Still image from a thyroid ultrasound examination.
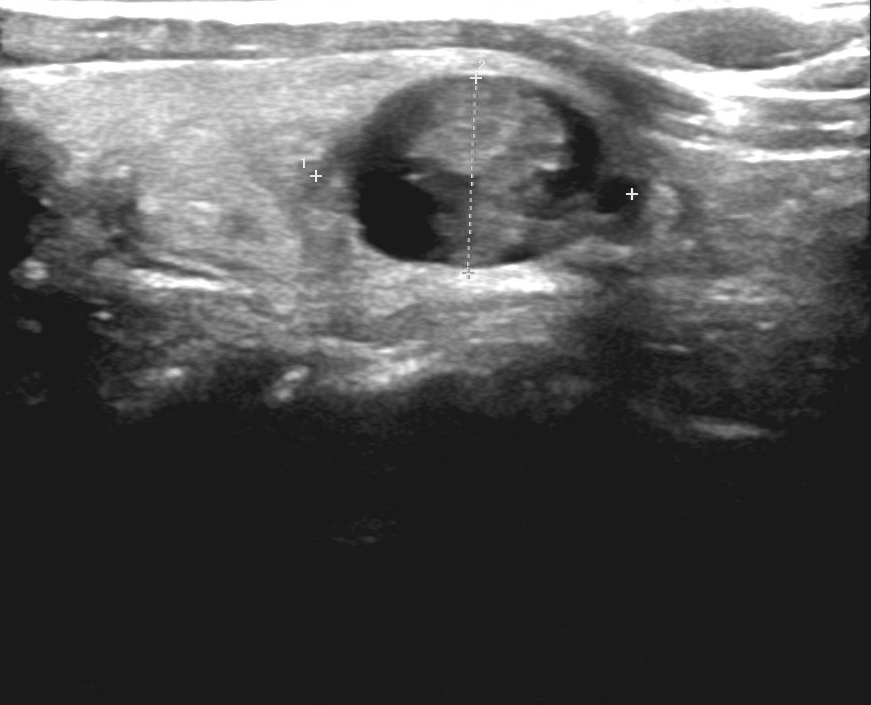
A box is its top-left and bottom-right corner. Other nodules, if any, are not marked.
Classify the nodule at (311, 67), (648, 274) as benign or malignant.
Biopsy result: benign.